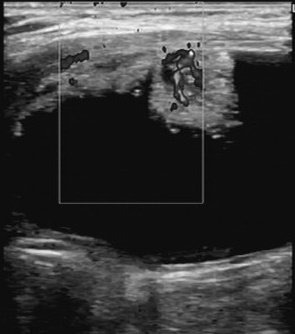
Still image from a thyroid ultrasound examination.
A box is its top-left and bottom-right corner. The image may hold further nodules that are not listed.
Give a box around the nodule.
(1, 34), (295, 262)
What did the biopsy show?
Benign on needle biopsy.